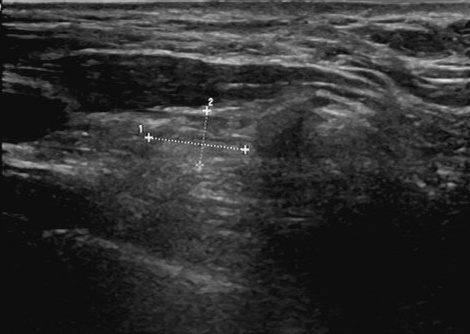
B-mode thyroid ultrasound.
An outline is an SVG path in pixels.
Nodule: M141 133L143 145L163 154L184 169L194 172H214L237 167L248 162L254 155L255 129L245 116L227 108L183 109L143 128Z
Biopsy result: benign